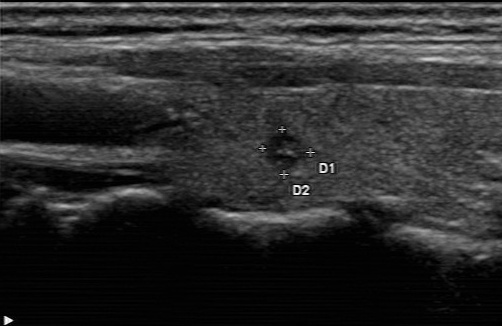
Grey-scale thyroid ultrasound image.
Calipers are visible.
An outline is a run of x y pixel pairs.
The nodule is at 280 129 264 140 261 146 261 151 279 174 290 179 302 182 313 174 318 165 308 144 302 137 287 130. Benign on needle biopsy.